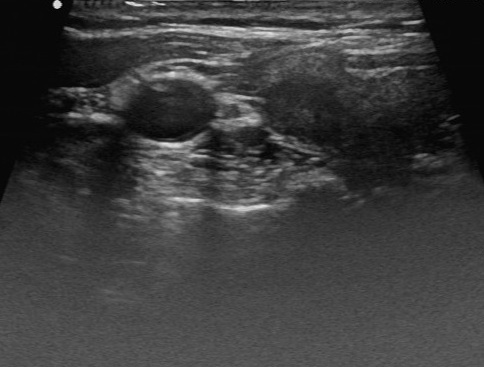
Neck ultrasound showing the thyroid, grey scale.
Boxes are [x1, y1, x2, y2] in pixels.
Ultrasound: The nodule is at [260, 70, 350, 153]. It spans about a fifth of the image width.
Biopsy: malignant.